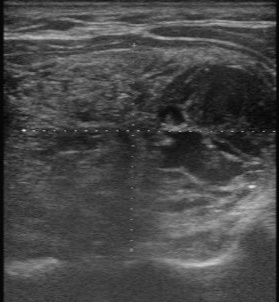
Still image from a thyroid ultrasound examination.
Calipers are visible.
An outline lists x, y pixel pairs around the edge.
nodule: [38, 74, 16, 116, 16, 135, 31, 185, 68, 223, 116, 245, 179, 254, 232, 234, 254, 209, 274, 124, 268, 85, 245, 58, 214, 47, 107, 43, 71, 53]
biopsy: benign